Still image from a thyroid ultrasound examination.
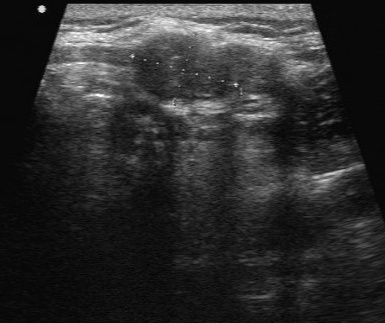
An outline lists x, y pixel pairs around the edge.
There is a thyroid nodule at [128, 54, 128, 65, 138, 90, 162, 105, 180, 107, 196, 103, 235, 103, 251, 97, 256, 48, 247, 42, 235, 39, 216, 44, 196, 30, 166, 30, 142, 37]. Needle biopsy: malignant.